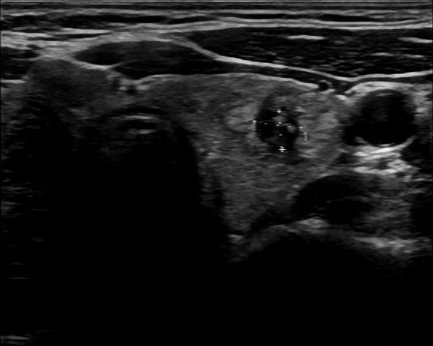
Grey-scale thyroid ultrasound image.
Calipers have been placed.
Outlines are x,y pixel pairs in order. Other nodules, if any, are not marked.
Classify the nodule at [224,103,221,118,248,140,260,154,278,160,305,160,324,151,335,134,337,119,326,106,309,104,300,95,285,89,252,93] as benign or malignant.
It was malignant on biopsy.